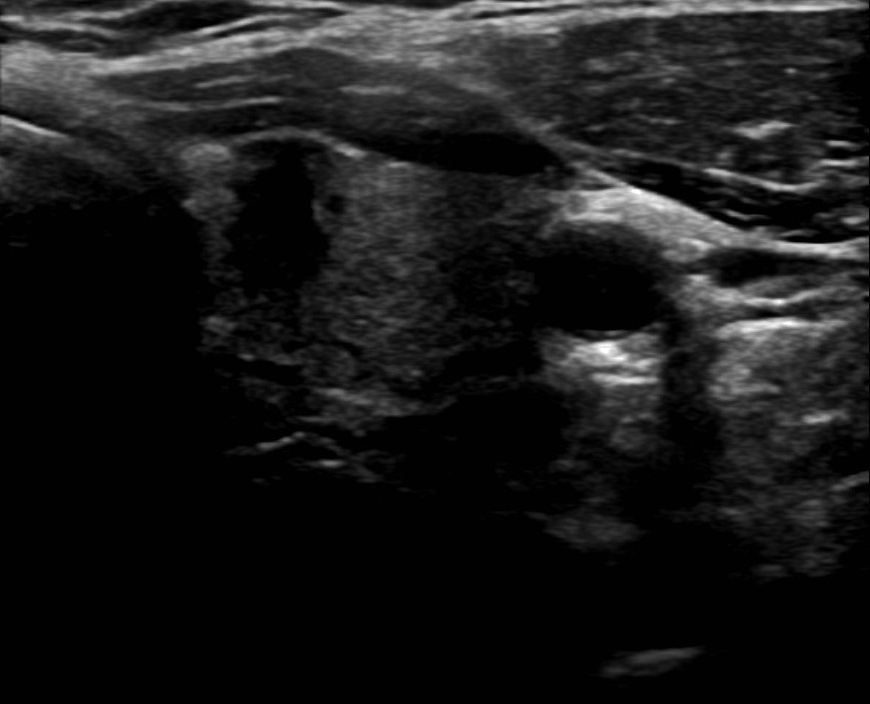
Still image from a thyroid ultrasound examination.
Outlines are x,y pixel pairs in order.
Findings: Thyroid nodule: [250,127,228,134,218,165,222,252,243,321,271,343,303,346,321,276,336,249,344,217,335,154,317,136]. Its width is about an eighth of the image's.
Cytology: malignant.